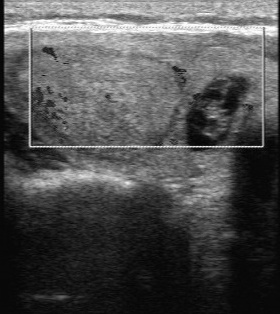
Ultrasound image of the thyroid gland.
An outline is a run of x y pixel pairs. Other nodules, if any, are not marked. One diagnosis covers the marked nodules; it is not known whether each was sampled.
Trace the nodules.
One lobed outline is marked, which may hold touching nodules: 13 71 14 82 50 132 118 160 153 153 187 106 186 150 221 152 236 132 252 85 251 74 232 70 204 81 191 97 190 77 177 63 92 41 36 40.
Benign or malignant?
One diagnosis is recorded for this image: benign.